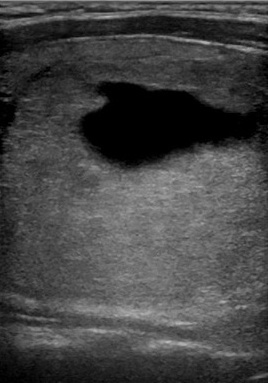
Grey-scale thyroid ultrasound image.
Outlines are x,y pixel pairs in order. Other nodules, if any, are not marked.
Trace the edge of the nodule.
[78,120,83,151,108,167,147,168,196,154,242,151,264,144,268,136,268,106,263,103,229,106,196,90,121,77,95,81,81,103]
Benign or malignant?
Benign.